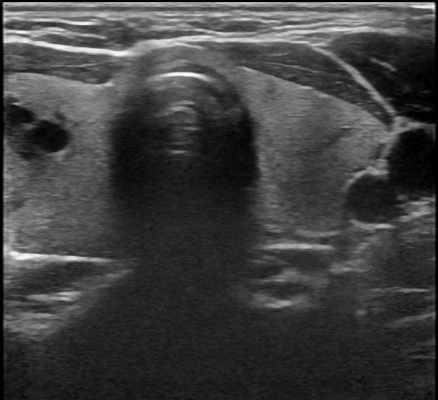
Grey-scale thyroid ultrasound image.
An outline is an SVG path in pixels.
Ultrasound: Thyroid nodule: M5 97L2 107V134L10 150L19 157L32 163L43 162L61 154L74 142V126L67 116L45 106L18 101L9 96Z.
Biopsy: benign.